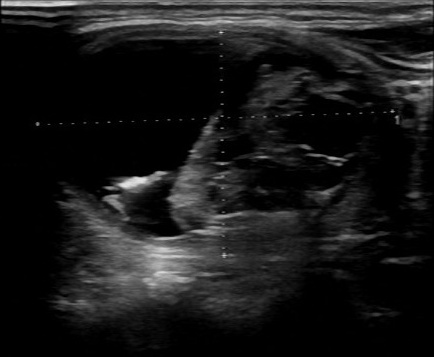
B-mode thyroid ultrasound.
Calipers have been placed.
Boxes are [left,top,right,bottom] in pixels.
Ultrasound: A nodule is marked at [52,26,398,254]. It spans about three quarters of the image width.
Biopsy: benign.